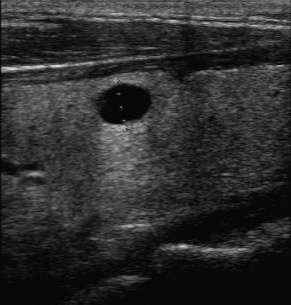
Still image from a thyroid ultrasound examination.
Calipers are visible.
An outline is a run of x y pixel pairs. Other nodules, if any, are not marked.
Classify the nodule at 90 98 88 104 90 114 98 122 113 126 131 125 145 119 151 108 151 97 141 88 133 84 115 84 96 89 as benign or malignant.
It was benign on biopsy.